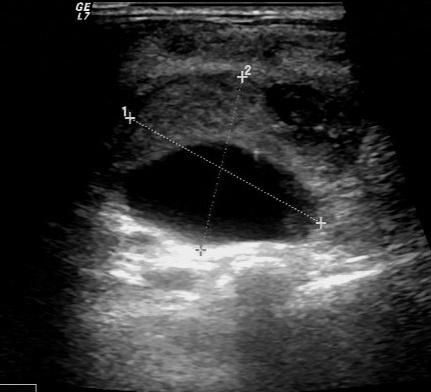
Thyroid sonogram, B-mode.
The image carries calipers.
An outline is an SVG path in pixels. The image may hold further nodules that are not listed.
A thyroid nodule, benign on biopsy, at M127 95L109 144L108 184L133 228L195 248L277 244L366 268L427 254L430 240L411 170L383 102L365 84L310 72L190 70L146 76Z.